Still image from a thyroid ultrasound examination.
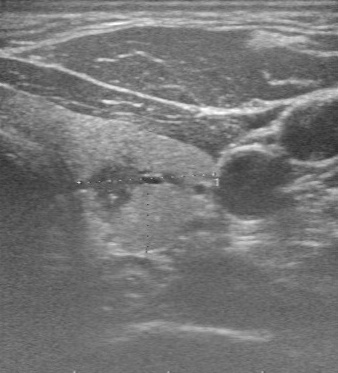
Calipers have been placed.
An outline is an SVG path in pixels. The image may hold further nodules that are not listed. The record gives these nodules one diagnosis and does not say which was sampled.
Ultrasound: One lobed outline is marked, which may hold touching nodules: M74 189H87L91 203L114 215L130 202L132 192L144 185H172L174 190L186 191L188 182L177 172L149 167L140 170L136 165L141 158L124 141L113 158L104 159L76 179Z.
Diagnosis: malignant, recorded for the image as a whole.